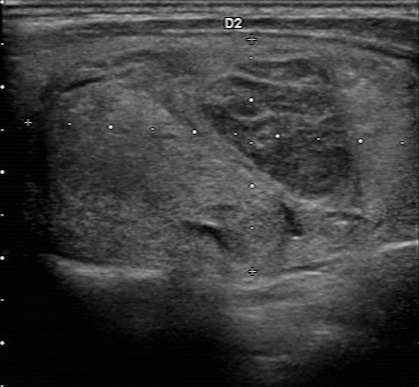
Thyroid sonogram, B-mode.
Calipers are visible.
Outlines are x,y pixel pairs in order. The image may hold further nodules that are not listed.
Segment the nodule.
[414,88,383,54,322,38,119,59,73,77,22,117,5,154,12,202,51,251,84,263,255,272,410,241,419,195]
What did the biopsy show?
Benign.